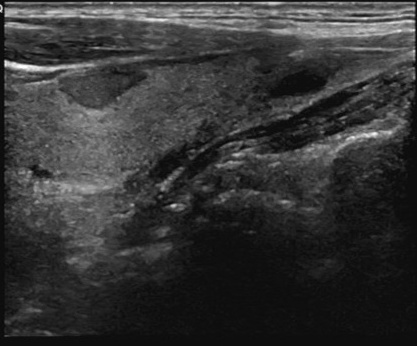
B-mode ultrasound of the thyroid.
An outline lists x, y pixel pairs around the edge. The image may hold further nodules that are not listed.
{"nodules": [{"outline": [136, 80, 129, 69, 117, 65, 92, 66, 74, 70, 62, 76, 58, 92, 66, 104, 83, 112, 103, 111, 117, 104, 129, 95]}], "biopsy": "benign"}